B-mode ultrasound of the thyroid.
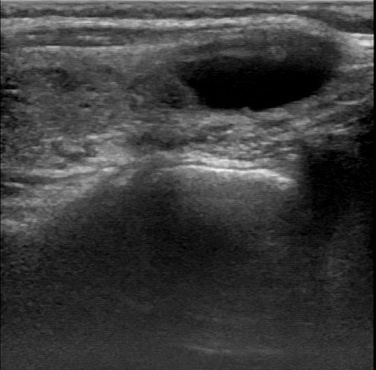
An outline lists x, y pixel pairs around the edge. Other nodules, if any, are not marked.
There is a thyroid nodule at [351, 79, 337, 40, 276, 28, 242, 29, 151, 59, 126, 92, 131, 117, 212, 124, 290, 114]. Benign on needle biopsy.